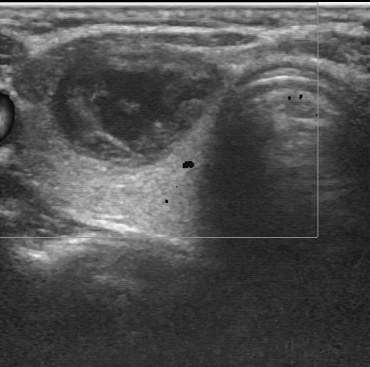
Thyroid ultrasound.
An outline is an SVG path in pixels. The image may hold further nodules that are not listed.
The nodule is at M209 59L199 51L178 48L69 56L48 80L41 118L75 159L137 164L164 153L211 105L215 78Z. Benign on needle biopsy.